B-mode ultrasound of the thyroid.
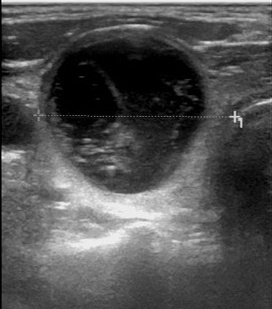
Calipers are visible.
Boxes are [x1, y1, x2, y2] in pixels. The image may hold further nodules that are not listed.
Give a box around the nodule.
[34, 24, 214, 196]
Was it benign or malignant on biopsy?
Biopsy result: benign.